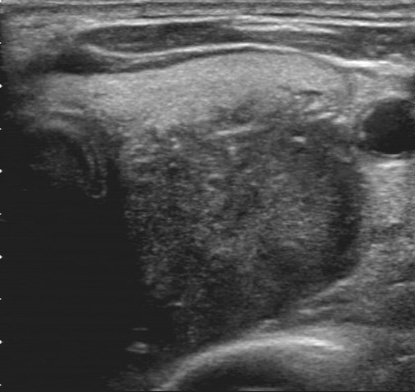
B-mode ultrasound of the thyroid.
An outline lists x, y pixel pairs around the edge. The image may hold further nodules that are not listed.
{"nodules": [{"outline": [351, 103, 314, 87, 281, 89, 268, 98, 139, 126, 120, 138, 114, 189, 128, 267, 138, 289, 176, 307, 184, 349, 214, 342, 308, 296, 359, 260, 364, 188]}], "biopsy": "malignant"}